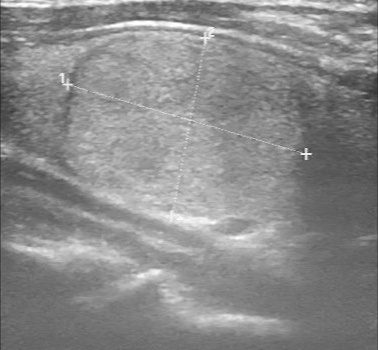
Grey-scale thyroid ultrasound image.
Calipers have been placed.
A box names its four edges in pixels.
nodule: left=62, top=34, right=300, bottom=224
biopsy: benign